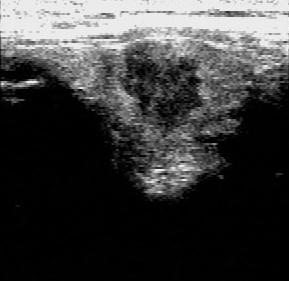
B-mode ultrasound of the thyroid.
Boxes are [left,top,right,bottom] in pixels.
Nodule: [113,36,206,137]
Biopsy result: malignant